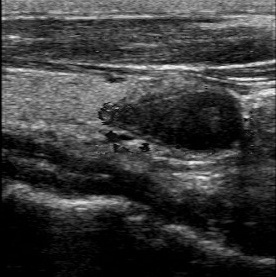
Neck ultrasound showing the thyroid, grey scale.
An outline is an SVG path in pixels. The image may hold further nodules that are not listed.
Findings: A focal thyroid nodule is seen at M246 135L241 99L231 91L217 86L140 93L104 103L97 112L101 120L145 144L188 159L206 158L230 150L243 142Z.
Cytology: benign.